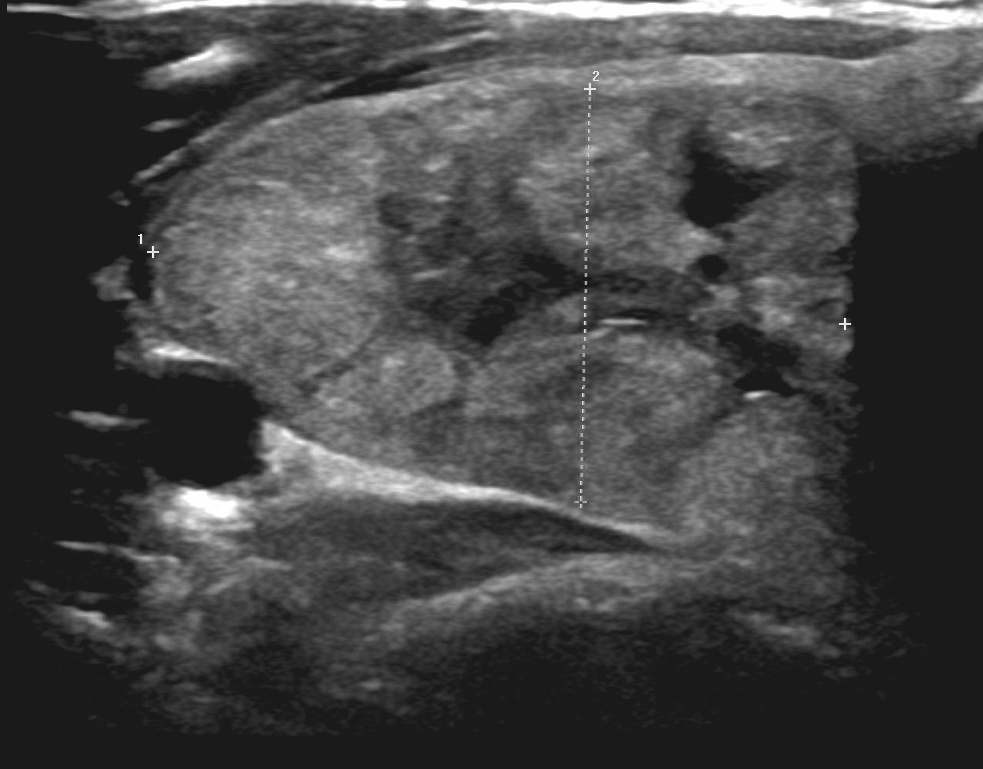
B-mode ultrasound of the thyroid.
Calipers have been placed.
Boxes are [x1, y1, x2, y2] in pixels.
Location: [155, 71, 851, 524]
Cytology: benign